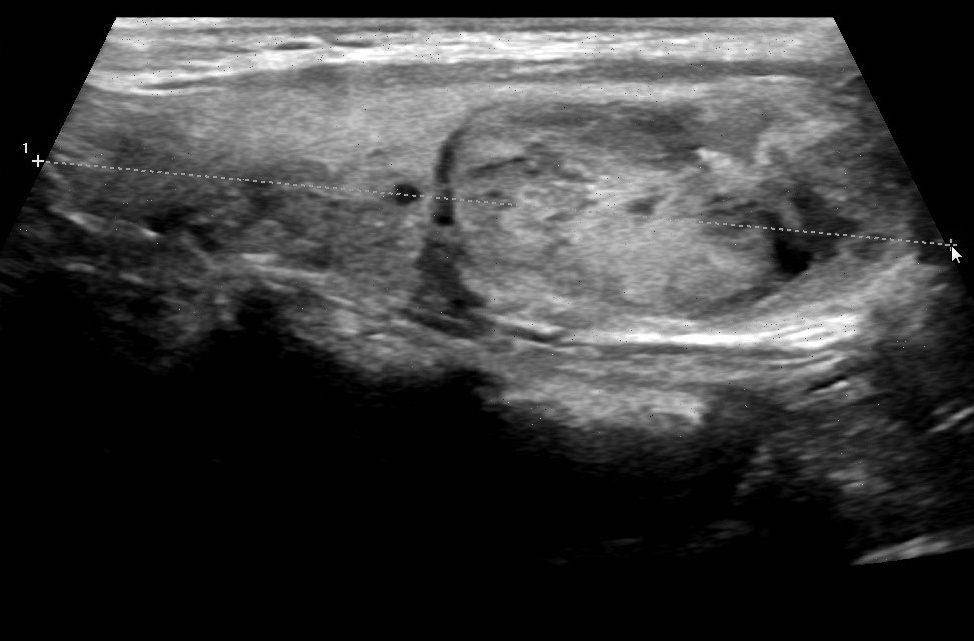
B-mode ultrasound of the thyroid.
Calipers are visible.
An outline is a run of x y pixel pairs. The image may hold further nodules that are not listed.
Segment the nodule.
904 169 878 120 844 102 499 107 462 119 447 141 449 203 470 261 503 293 586 325 697 321 849 293 884 270 912 232
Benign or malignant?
Cytology from needle biopsy was benign.